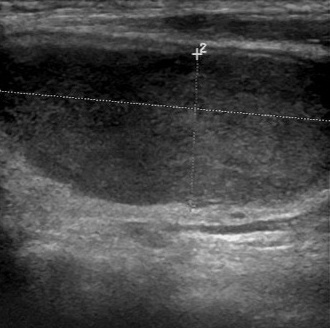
Thyroid sonogram, B-mode.
Calipers are visible.
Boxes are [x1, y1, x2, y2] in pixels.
A focal thyroid nodule is seen at [0, 40, 330, 214]. Cytology from needle biopsy was benign.